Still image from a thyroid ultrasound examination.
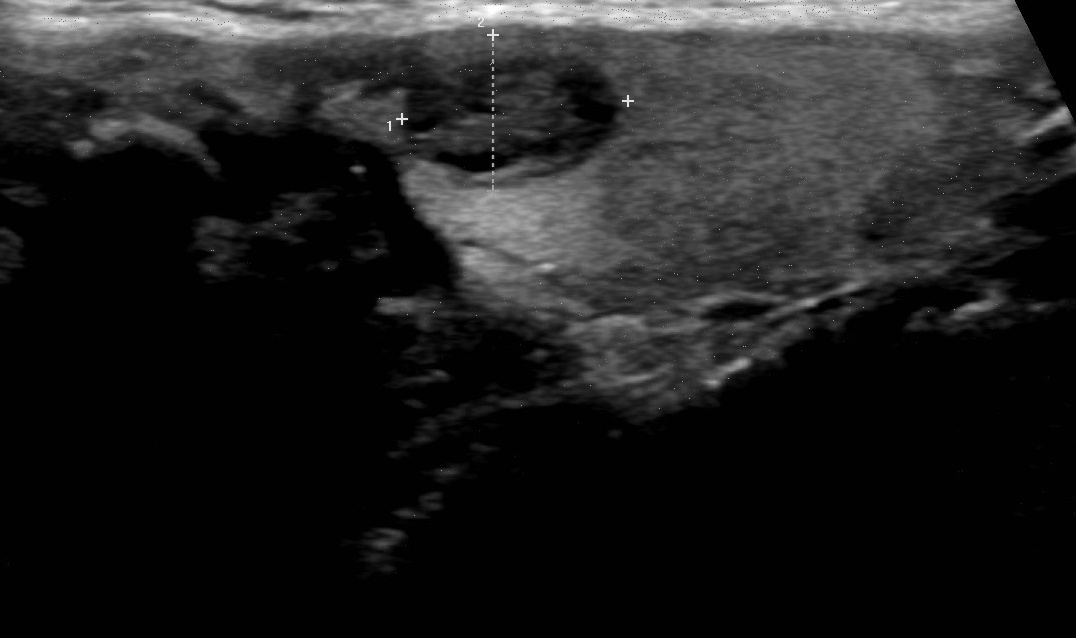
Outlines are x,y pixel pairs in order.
The nodule is at [628,108,617,85,600,68,533,57,454,73,419,92,399,111,407,151,478,186,526,189,578,175,610,152,625,135]. It was benign on biopsy.